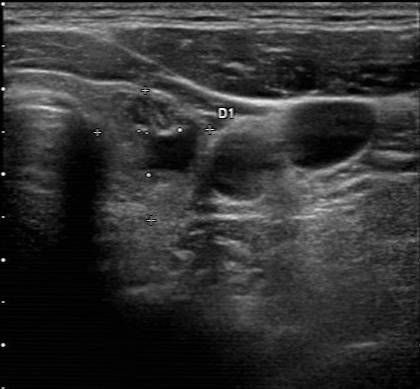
Neck ultrasound showing the thyroid, grey scale.
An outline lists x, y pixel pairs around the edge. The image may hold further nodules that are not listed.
{"nodules": [{"outline": [136, 94, 126, 102, 116, 118, 111, 147, 114, 163, 127, 174, 153, 181, 168, 181, 185, 176, 197, 163, 201, 151, 201, 127, 198, 120, 183, 104, 167, 96, 146, 91]}], "biopsy": "benign"}